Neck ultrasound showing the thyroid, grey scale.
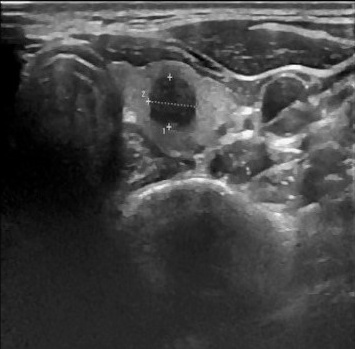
The image carries calipers.
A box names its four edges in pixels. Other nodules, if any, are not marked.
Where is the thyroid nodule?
left=147, top=62, right=199, bottom=131
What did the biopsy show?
Benign.